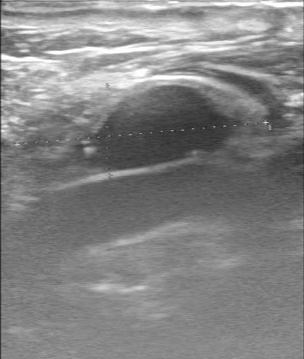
Still image from a thyroid ultrasound examination.
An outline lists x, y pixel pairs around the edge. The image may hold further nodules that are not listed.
{"nodules": [{"outline": [241, 126, 211, 94, 188, 84, 153, 84, 119, 99, 76, 143, 81, 155, 92, 163, 115, 169, 163, 168, 220, 153, 234, 140]}], "biopsy": "benign"}